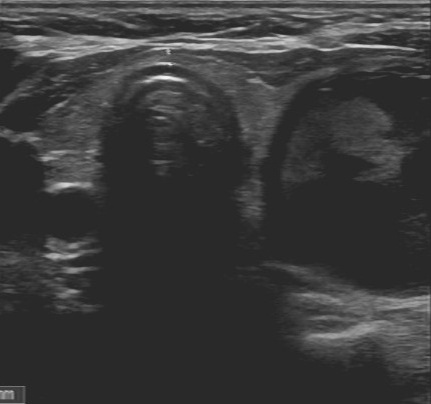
Neck ultrasound showing the thyroid, grey scale.
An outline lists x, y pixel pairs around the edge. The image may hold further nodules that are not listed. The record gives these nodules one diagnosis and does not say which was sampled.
Findings: Two nodules are marked, from left to right: [44, 190, 45, 237, 62, 243, 78, 244, 93, 236, 97, 219, 97, 195, 85, 186, 77, 185, 63, 186, 53, 192]; [430, 68, 397, 63, 343, 69, 299, 86, 290, 96, 258, 165, 258, 247, 267, 263, 303, 268, 389, 297, 431, 295].
Recorded diagnosis: benign, recorded for the image as a whole.